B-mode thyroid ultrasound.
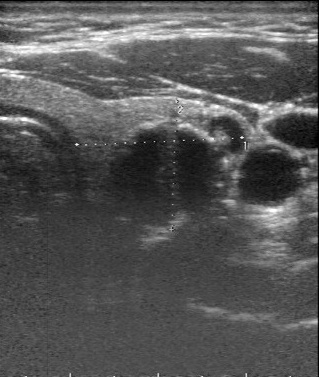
Calipers have been placed.
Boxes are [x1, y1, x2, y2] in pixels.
nodule: [99, 101, 245, 234]
biopsy: benign